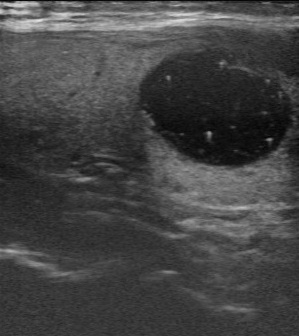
B-mode thyroid ultrasound.
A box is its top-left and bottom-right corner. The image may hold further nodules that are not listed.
A thyroid nodule, benign on biopsy, at (136, 43), (294, 171).